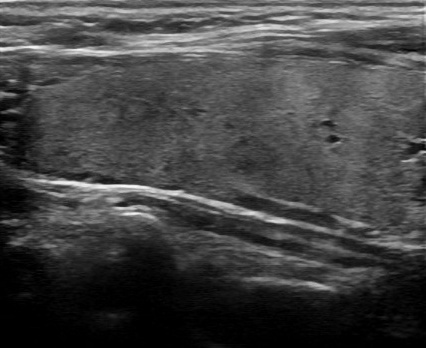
Thyroid sonogram, B-mode.
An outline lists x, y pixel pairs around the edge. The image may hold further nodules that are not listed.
Thyroid nodule: [317, 117, 312, 124, 317, 138, 326, 145, 339, 145, 342, 142, 337, 120, 333, 117]. The diagnosis on record is benign.